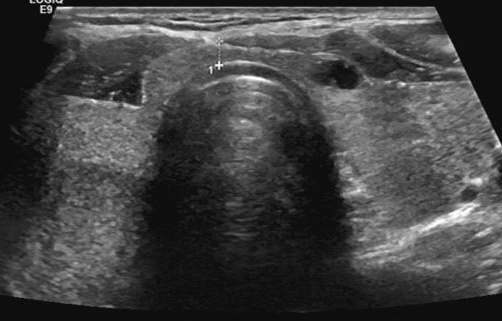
Neck ultrasound showing the thyroid, grey scale.
Calipers are visible.
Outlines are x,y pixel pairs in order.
Findings: A nodule is marked at [305,66,306,73,309,78,323,86,339,90,354,90,361,87,365,81,363,69,358,64,345,57,314,58,310,60].
Recorded diagnosis: benign.